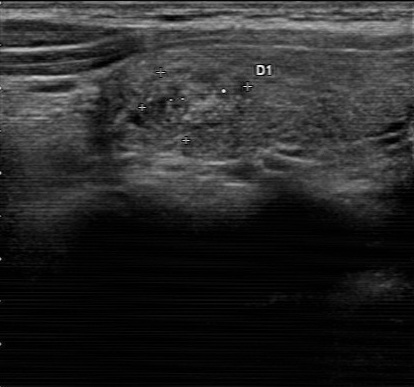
Thyroid sonogram, B-mode.
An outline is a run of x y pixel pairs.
Biopsy-proven malignant nodule at 102 90 103 111 113 128 134 141 157 145 203 141 222 134 238 123 244 88 236 79 192 61 150 59 133 62 120 70. Its width is about a third of the image's.